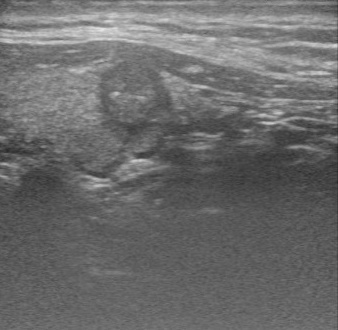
B-mode ultrasound of the thyroid.
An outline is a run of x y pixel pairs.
Findings: The nodule is at 110 61 99 70 96 76 95 97 99 122 127 157 135 161 151 161 159 155 164 142 182 123 175 98 163 71 155 60 129 56.
Cytology: malignant.